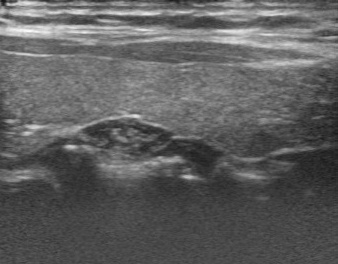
Neck ultrasound showing the thyroid, grey scale.
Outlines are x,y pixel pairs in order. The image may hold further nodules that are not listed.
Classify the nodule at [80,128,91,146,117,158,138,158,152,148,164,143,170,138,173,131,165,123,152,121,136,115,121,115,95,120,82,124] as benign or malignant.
It was benign on biopsy.